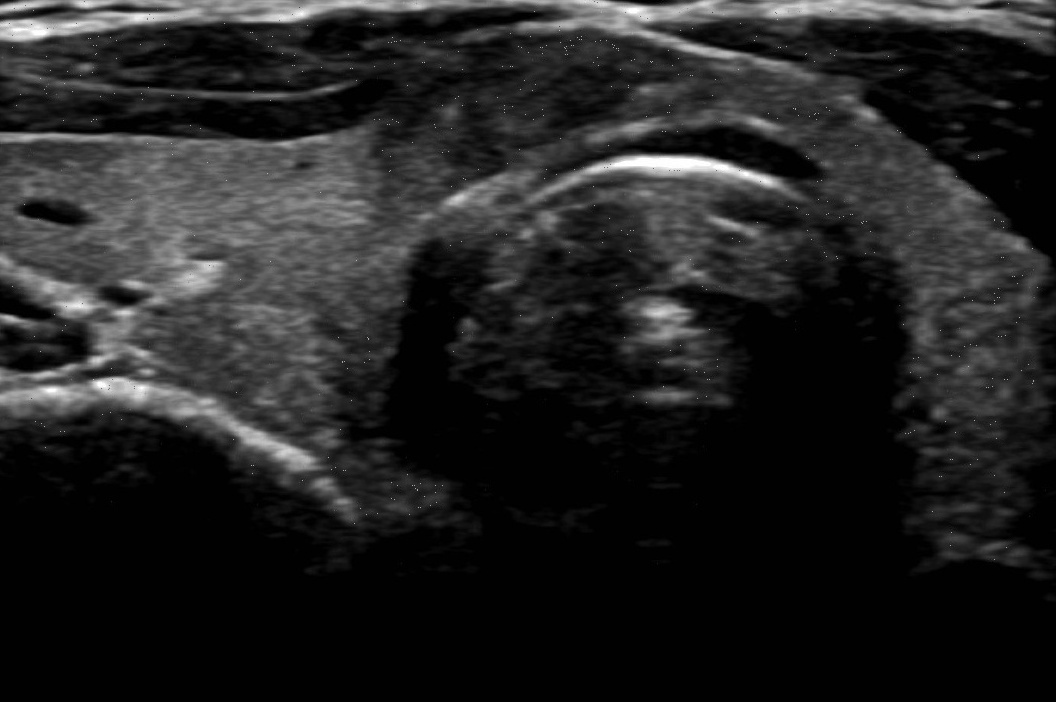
B-mode thyroid ultrasound.
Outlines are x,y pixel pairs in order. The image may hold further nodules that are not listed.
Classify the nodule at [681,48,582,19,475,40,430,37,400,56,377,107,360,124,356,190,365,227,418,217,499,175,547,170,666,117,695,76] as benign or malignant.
Malignant.